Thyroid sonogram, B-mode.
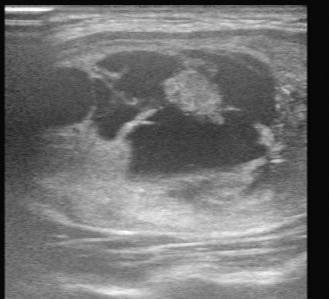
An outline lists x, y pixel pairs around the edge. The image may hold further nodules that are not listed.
{"nodules": [{"outline": [292, 98, 277, 70, 254, 53, 104, 55, 67, 63, 22, 89, 8, 117, 18, 171, 30, 181, 86, 200, 218, 203, 261, 189, 275, 173, 289, 143]}], "biopsy": "benign"}